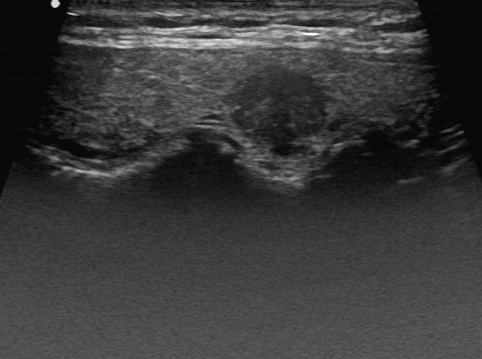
Still image from a thyroid ultrasound examination.
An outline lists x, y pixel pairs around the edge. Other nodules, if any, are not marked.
Biopsy-proven malignant nodule at [271, 62, 229, 80, 220, 101, 235, 124, 250, 160, 272, 177, 294, 179, 311, 166, 327, 164, 333, 148, 357, 132, 361, 118, 337, 106, 339, 90, 325, 79, 302, 68].